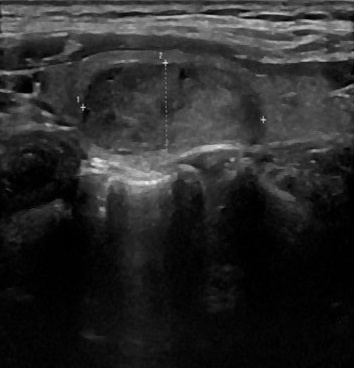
Grey-scale thyroid ultrasound image.
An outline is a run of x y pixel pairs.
Nodule: 81 90 77 125 88 143 111 155 133 159 150 153 177 156 212 145 252 147 269 135 267 108 253 85 239 73 212 63 119 62 92 72
Biopsy result: benign